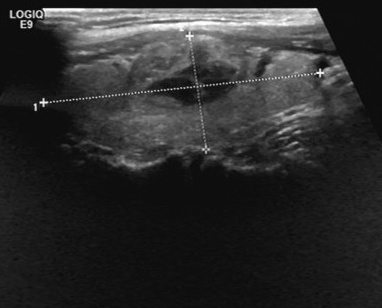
B-mode ultrasound of the thyroid.
The image carries calipers.
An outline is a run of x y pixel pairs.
A thyroid nodule, benign on biopsy, at 257 53 242 42 203 37 145 48 124 65 122 82 125 100 132 105 162 108 205 104 246 82 258 69. Its width is about a third of the image's.